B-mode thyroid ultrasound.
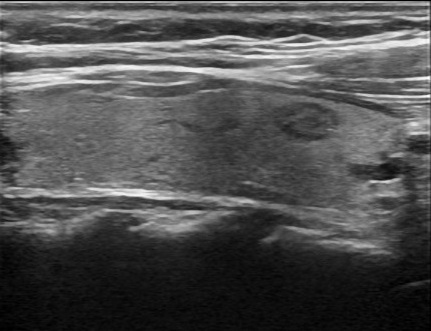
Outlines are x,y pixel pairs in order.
A focal thyroid nodule is seen at [267,114,276,130,288,141,299,144,311,144,327,140,337,135,344,123,340,113,323,104,310,100,296,99,285,101,268,109]. It spans about a sixth of the image width. Needle biopsy: benign.